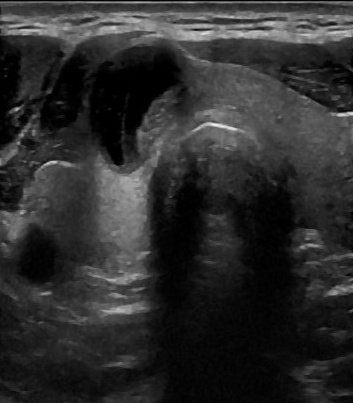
Neck ultrasound showing the thyroid, grey scale.
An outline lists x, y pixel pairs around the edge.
There is a thyroid nodule at [155, 44, 118, 51, 98, 63, 89, 77, 86, 104, 90, 133, 102, 160, 115, 172, 127, 174, 145, 165, 189, 115, 192, 99, 182, 60, 174, 52]. Biopsy result: benign.